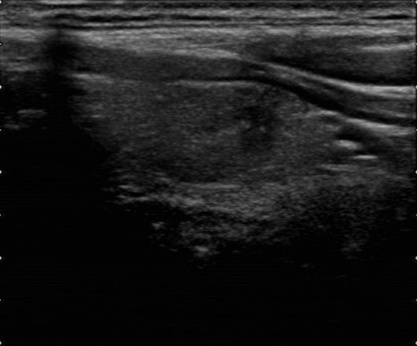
Grey-scale thyroid ultrasound image.
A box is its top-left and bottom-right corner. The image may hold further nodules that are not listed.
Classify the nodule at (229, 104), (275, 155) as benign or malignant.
Malignant.